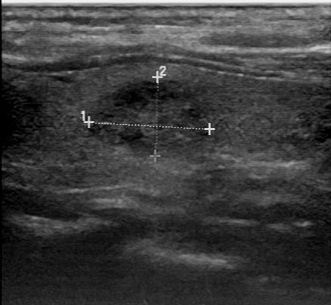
Neck ultrasound showing the thyroid, grey scale.
Calipers have been placed.
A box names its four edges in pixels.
A thyroid nodule, benign on biopsy, at left=87, top=81, right=204, bottom=154.